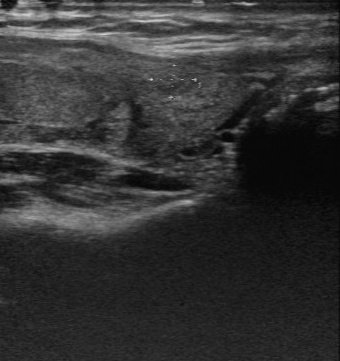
B-mode ultrasound of the thyroid.
Calipers have been placed.
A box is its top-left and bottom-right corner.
nodule: (141, 60), (201, 100)
biopsy: benign